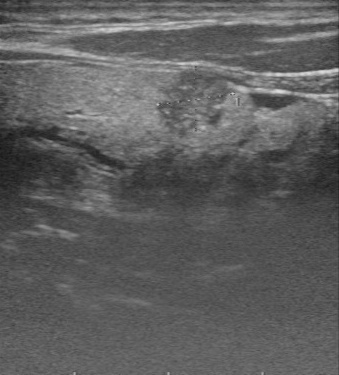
Neck ultrasound showing the thyroid, grey scale.
The image carries calipers.
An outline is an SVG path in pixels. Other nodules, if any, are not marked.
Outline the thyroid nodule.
M217 66L182 67L173 71L168 79L155 83L153 87L164 94L151 102L155 117L165 135L173 140H189L211 136L220 131L227 98L241 92Z
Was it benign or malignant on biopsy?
Malignant.